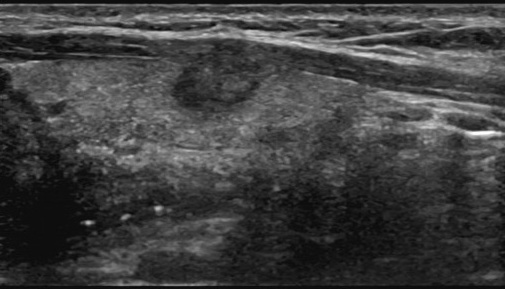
Still image from a thyroid ultrasound examination.
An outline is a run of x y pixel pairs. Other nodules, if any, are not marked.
A nodule is marked at 255 62 245 54 235 51 217 50 200 53 188 62 175 77 174 93 176 99 184 108 204 114 230 112 238 109 246 103 257 88 259 73. Its width is about a sixth of the image's. Cytology from needle biopsy was malignant.